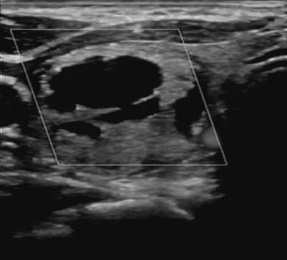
Ultrasound image of the thyroid gland.
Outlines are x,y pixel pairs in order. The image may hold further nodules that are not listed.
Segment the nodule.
[38,68,31,102,35,134,55,156,75,166,123,176,162,170,182,161,197,146,215,114,216,93,199,59,182,51,106,42,73,48]
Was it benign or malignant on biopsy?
It was benign on biopsy.